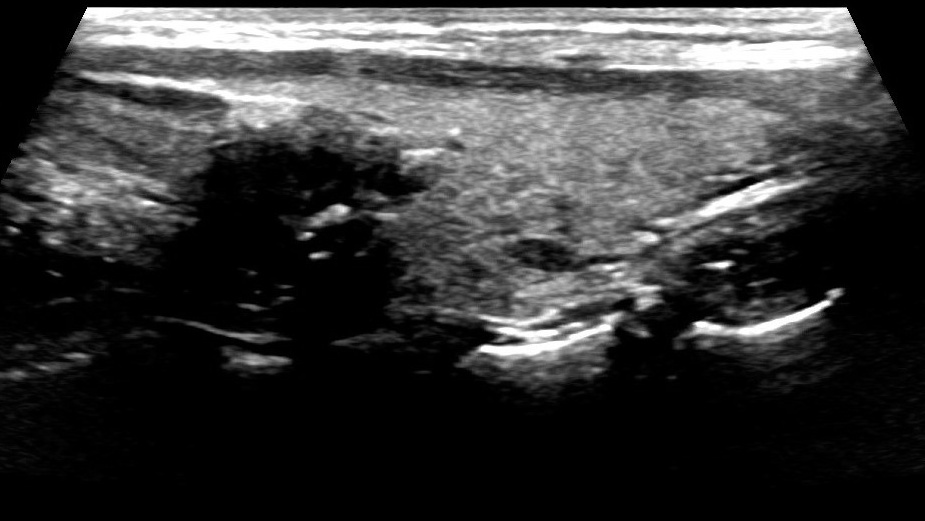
B-mode thyroid ultrasound.
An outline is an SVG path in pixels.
Finding: A focal thyroid nodule is seen at M438 165H411L401 135L313 104L209 138L201 162L178 163L172 222L52 241L23 220L0 372L150 333L211 347L226 375H265L371 334L411 273L380 222L407 209Z. It spans about half of the image width.
Biopsy outcome: benign.